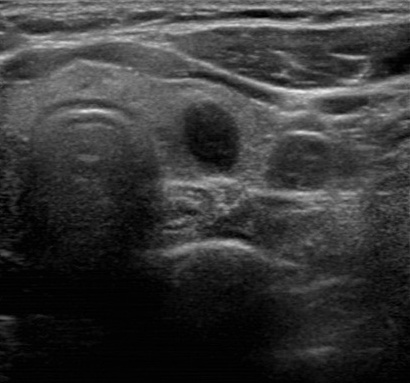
Neck ultrasound showing the thyroid, grey scale.
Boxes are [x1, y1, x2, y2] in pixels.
Biopsy-proven malignant nodule at [179, 95, 244, 170].